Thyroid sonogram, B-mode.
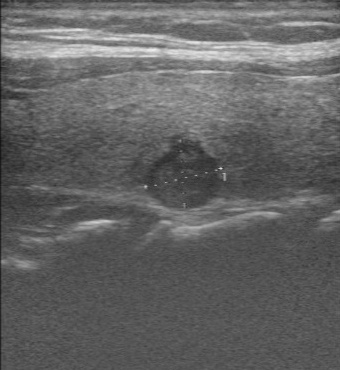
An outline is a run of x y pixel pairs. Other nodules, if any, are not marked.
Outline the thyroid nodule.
179 130 172 134 169 146 163 152 154 156 146 166 141 178 141 191 164 207 177 211 195 211 210 206 218 198 225 184 226 165 224 159 214 157 198 132
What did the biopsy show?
It was malignant on biopsy.